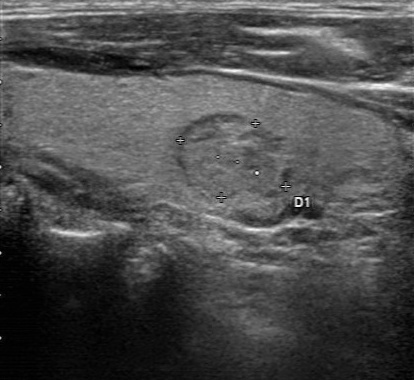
B-mode thyroid ultrasound.
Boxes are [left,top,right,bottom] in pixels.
There is a thyroid nodule at [180,114,289,201]. Its width is about a quarter of the image's. Biopsy result: benign.